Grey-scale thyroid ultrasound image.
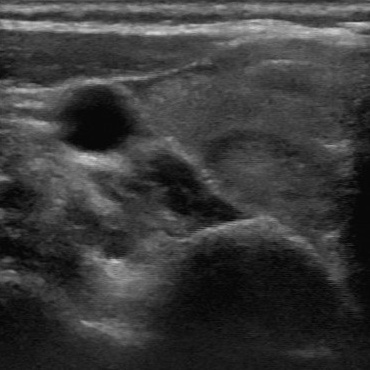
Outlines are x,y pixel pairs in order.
There is a thyroid nodule at [203,138,203,167,214,176,219,187,217,192,239,212,250,217,274,215,284,234,299,236,310,243,346,225,348,202,344,177,300,143,276,131,261,131,246,125,221,129]. Biopsy result: benign.